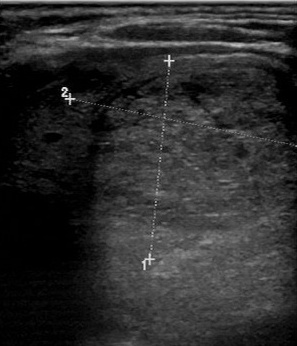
Thyroid sonogram, B-mode.
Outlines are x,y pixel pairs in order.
Thyroid nodule: [297,74,258,55,109,57,55,72,23,107,4,152,1,191,14,224,41,252,107,273,137,272,269,233,297,209]. Needle biopsy: benign.